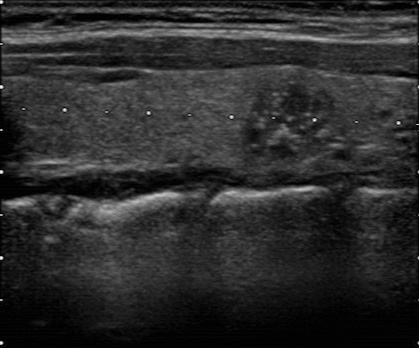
Still image from a thyroid ultrasound examination.
Calipers are visible.
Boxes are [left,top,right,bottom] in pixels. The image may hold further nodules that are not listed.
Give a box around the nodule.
[239,75,384,171]
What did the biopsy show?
Malignant.